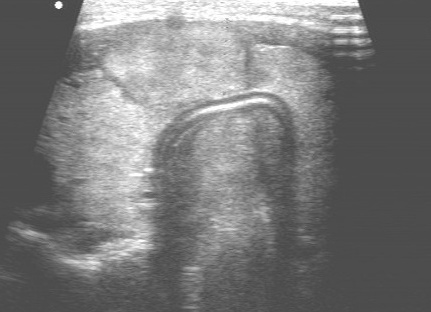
Neck ultrasound showing the thyroid, grey scale.
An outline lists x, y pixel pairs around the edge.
Finding: There is a thyroid nodule at [251, 57, 247, 43, 229, 30, 209, 26, 180, 34, 151, 37, 109, 53, 103, 67, 127, 95, 148, 103, 191, 103, 214, 97, 246, 81]. Its width is about a third of the image's.
Biopsy outcome: benign.